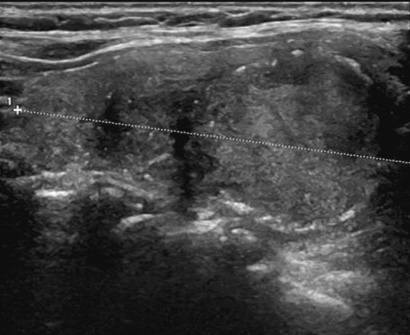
B-mode thyroid ultrasound.
Calipers are visible.
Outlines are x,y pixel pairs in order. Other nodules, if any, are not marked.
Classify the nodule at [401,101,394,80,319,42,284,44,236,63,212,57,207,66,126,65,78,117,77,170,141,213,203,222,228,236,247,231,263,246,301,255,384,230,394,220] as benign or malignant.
It was malignant on biopsy.